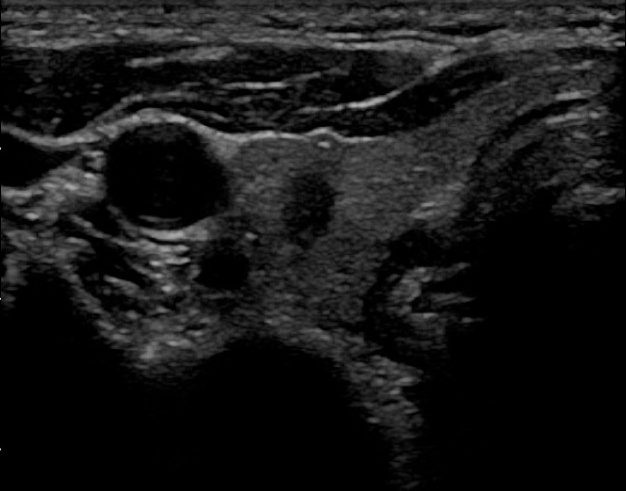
Neck ultrasound showing the thyroid, grey scale.
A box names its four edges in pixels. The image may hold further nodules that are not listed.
The nodule is at left=278, top=163, right=340, bottom=253. Needle biopsy: malignant.